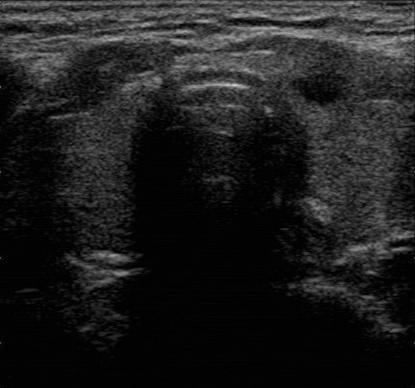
Neck ultrasound showing the thyroid, grey scale.
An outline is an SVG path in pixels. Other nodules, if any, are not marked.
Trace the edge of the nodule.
M299 81L303 97L319 102L329 101L337 98L343 88L342 76L337 70L333 68L311 69Z
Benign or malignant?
Recorded diagnosis: malignant.